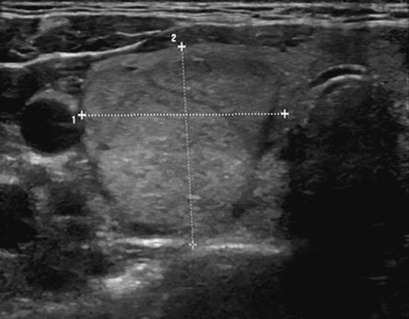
Grey-scale thyroid ultrasound image.
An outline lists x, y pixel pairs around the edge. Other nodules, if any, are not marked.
{"nodules": [{"outline": [179, 75, 148, 81, 99, 142, 93, 190, 134, 231, 185, 239, 220, 223, 246, 203, 254, 169, 244, 131, 222, 106]}], "biopsy": "benign"}